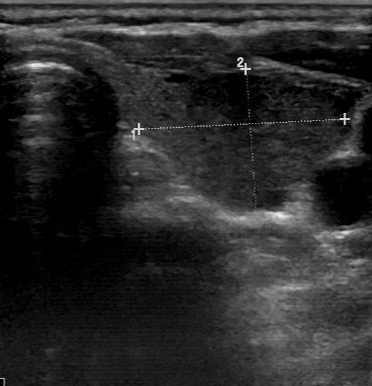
Still image from a thyroid ultrasound examination.
Calipers have been placed.
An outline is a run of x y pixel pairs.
Finding: The nodule is at 140 97 139 131 203 199 243 213 274 213 290 205 341 147 351 109 351 86 312 81 293 73 161 77.
Biopsy outcome: benign.